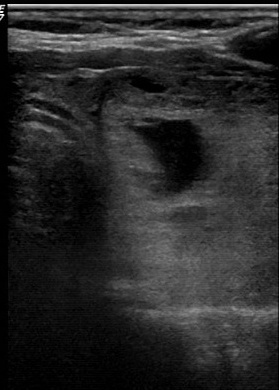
Neck ultrasound showing the thyroid, grey scale.
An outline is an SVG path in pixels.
nodule: M127 122L125 130L139 148L147 180L158 196L173 199L205 185L211 172L212 163L210 150L201 129L197 125L188 121Z
biopsy: benign